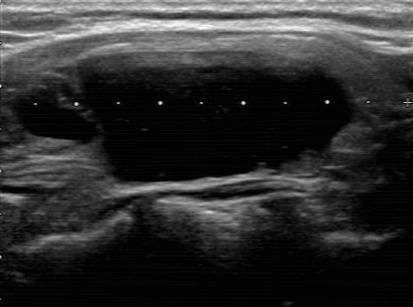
Thyroid sonogram, B-mode.
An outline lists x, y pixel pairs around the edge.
A focal thyroid nodule is seen at [11, 106, 26, 135, 69, 149, 114, 180, 138, 187, 312, 169, 336, 153, 362, 109, 351, 85, 320, 61, 266, 50, 100, 53, 59, 65, 25, 86]. Benign on needle biopsy.